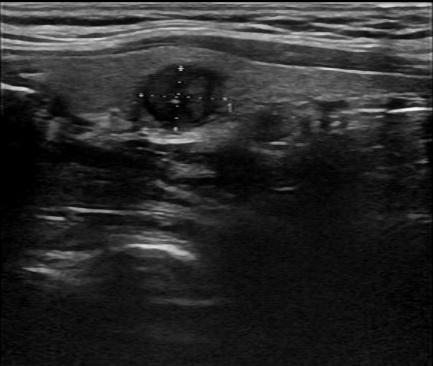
Still image from a thyroid ultrasound examination.
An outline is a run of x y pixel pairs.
A nodule is marked at 212 68 192 63 174 63 154 72 136 91 134 114 137 120 149 128 167 134 183 134 210 123 219 114 225 92 225 86 219 73. Malignant on needle biopsy.